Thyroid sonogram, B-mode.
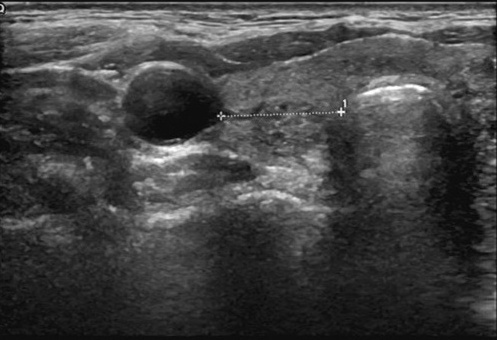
Calipers have been placed.
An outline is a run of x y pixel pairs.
Location: 310 61 275 57 263 64 235 70 221 79 219 99 233 144 251 159 272 163 286 161 305 151 342 118 345 94 341 83 330 72
Cytology: benign